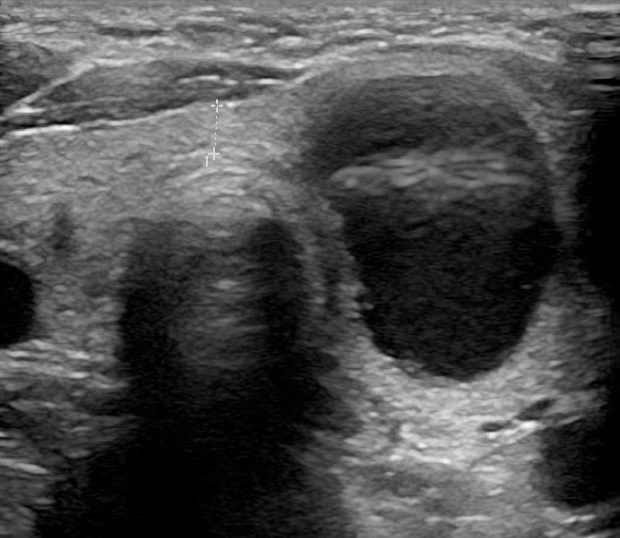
Neck ultrasound showing the thyroid, grey scale.
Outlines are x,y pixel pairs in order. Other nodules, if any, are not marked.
Biopsy-proven benign nodule at [363,78,316,122,303,149,306,223,323,291,343,322,406,374,442,387,493,377,518,348,559,267,560,216,537,122,507,83,419,71]. Its width is about two fifths of the image's.